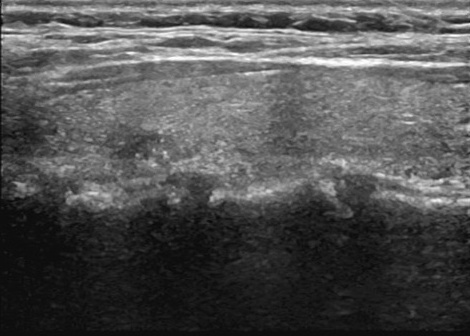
Thyroid sonogram, B-mode.
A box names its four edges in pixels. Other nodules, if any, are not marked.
The nodule is at left=93, top=116, right=181, bottom=181. Cytology from needle biopsy was malignant.